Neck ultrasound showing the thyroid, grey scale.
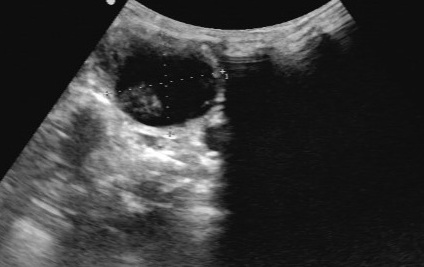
Calipers have been placed.
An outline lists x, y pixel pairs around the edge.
The nodule is at [92, 55, 101, 73, 113, 87, 121, 109, 139, 125, 170, 128, 200, 116, 214, 99, 217, 78, 207, 59, 175, 38, 117, 31, 106, 36]. Cytology from needle biopsy was benign.